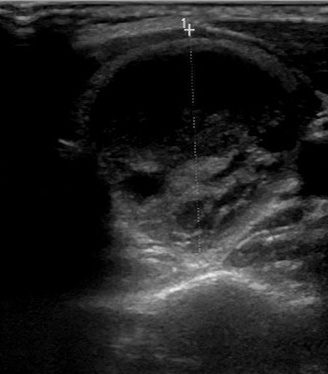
Thyroid sonogram, B-mode.
The image carries calipers.
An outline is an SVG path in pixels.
Nodule: M135 47L90 91L93 175L143 245L176 260L220 261L303 187V156L313 134L308 101L290 80L225 42L188 37Z
Biopsy result: benign